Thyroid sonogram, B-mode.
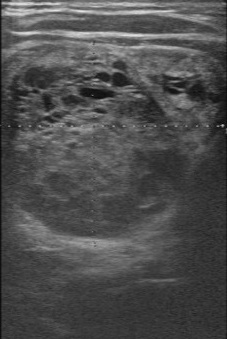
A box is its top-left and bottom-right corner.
A thyroid nodule, benign on biopsy, at (0, 38), (227, 243).